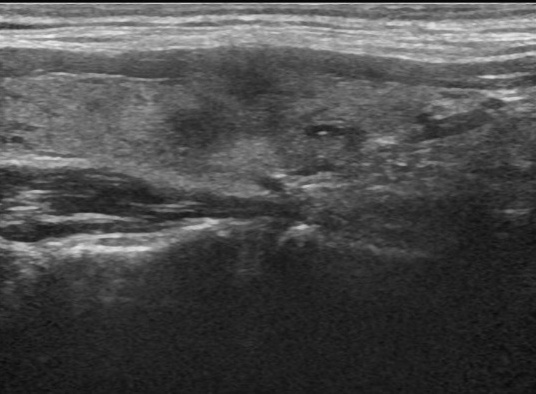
Still image from a thyroid ultrasound examination.
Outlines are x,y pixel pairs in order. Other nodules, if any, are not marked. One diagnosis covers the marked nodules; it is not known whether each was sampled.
One lobed outline is marked, which may hold touching nodules: [167,114,184,142,212,145,262,136,289,158,332,165,359,159,373,138,362,130,333,123,310,126,313,117,337,100,317,75,301,70,224,68,220,98,195,94,193,107]. One diagnosis is recorded for this image: benign.